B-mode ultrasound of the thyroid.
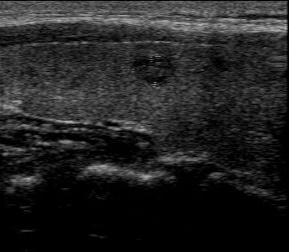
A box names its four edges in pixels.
Findings: A focal thyroid nodule is seen at left=129, top=55, right=171, bottom=87. Its width is about an eighth of the image's.
Cytology: benign.